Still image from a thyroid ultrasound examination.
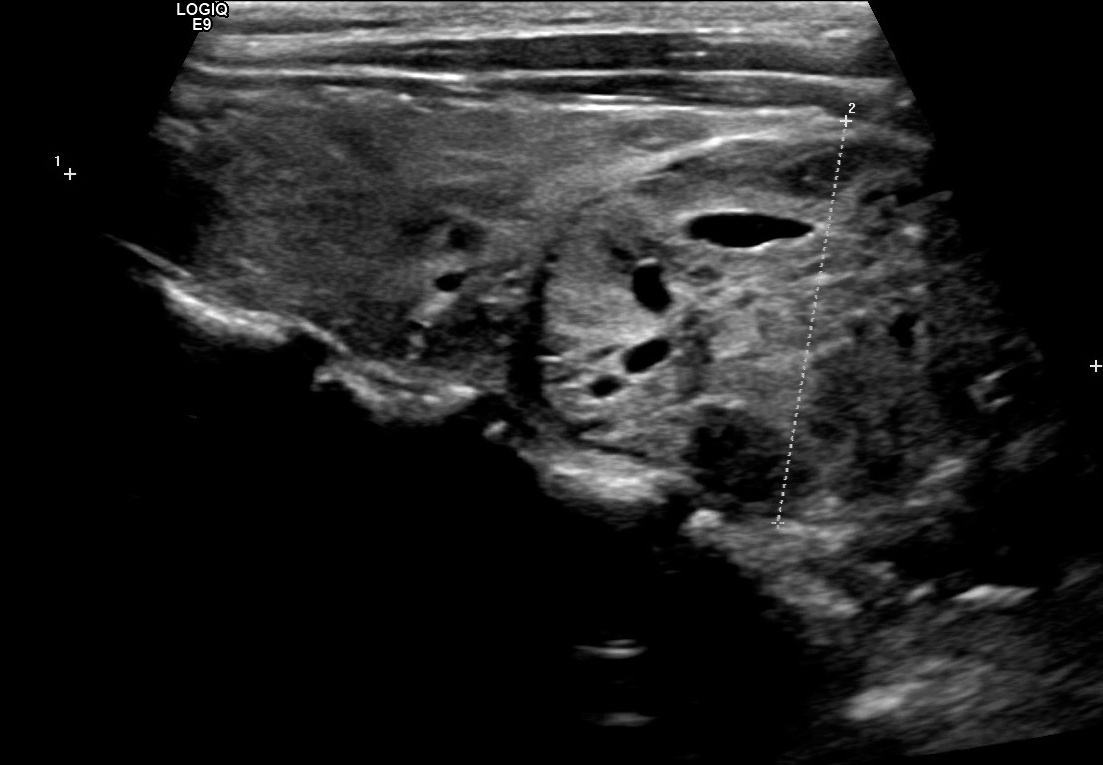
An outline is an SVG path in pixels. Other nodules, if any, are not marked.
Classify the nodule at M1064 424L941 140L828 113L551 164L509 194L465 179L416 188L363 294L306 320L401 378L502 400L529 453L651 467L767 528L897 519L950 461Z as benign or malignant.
Benign.